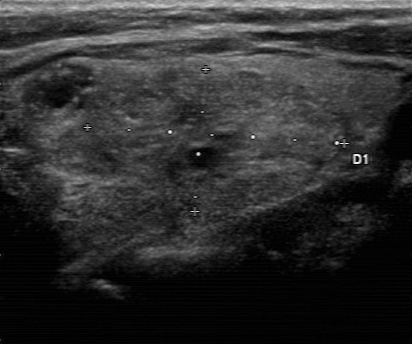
Still image from a thyroid ultrasound examination.
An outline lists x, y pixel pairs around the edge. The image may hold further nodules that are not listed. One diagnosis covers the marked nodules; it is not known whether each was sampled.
There are two marked nodules (left to right): [107, 62, 67, 60, 21, 77, 10, 101, 18, 140, 43, 147, 72, 138, 96, 118, 100, 112]; [341, 126, 323, 105, 287, 92, 185, 116, 157, 135, 154, 185, 194, 208, 236, 211, 274, 204, 314, 189, 335, 171, 343, 149]. One diagnosis is recorded for this image: benign.